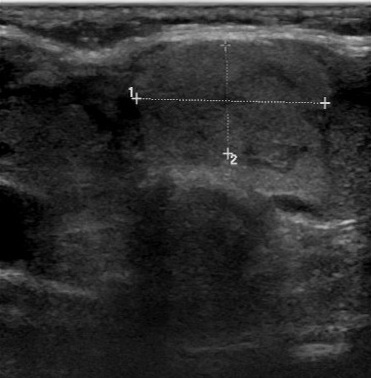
Grey-scale thyroid ultrasound image.
The image carries calipers.
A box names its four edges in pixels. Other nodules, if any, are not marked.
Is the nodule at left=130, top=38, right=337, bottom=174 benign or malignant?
It was benign on biopsy.